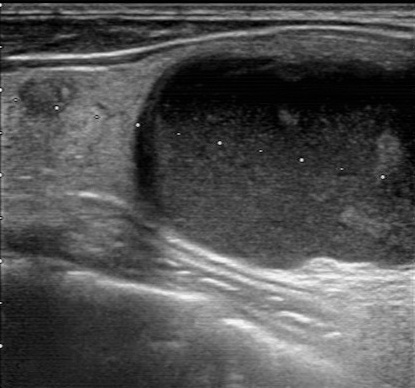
B-mode ultrasound of the thyroid.
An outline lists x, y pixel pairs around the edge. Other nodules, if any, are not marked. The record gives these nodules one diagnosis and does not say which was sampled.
{"nodules": [{"outline": [9, 98, 26, 119, 56, 118, 76, 102, 79, 77, 64, 71, 31, 68, 15, 80]}, {"outline": [145, 91, 125, 162, 146, 206, 186, 236, 233, 260, 283, 268, 415, 268, 415, 74, 404, 63, 192, 55]}], "recorded_diagnosis": "benign"}